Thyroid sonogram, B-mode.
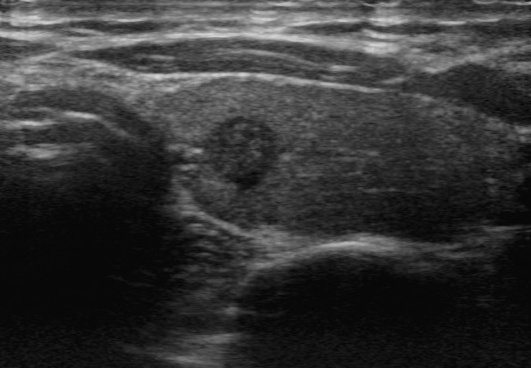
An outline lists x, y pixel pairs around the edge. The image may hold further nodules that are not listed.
The nodule is at [273, 128, 246, 109, 232, 105, 228, 109, 231, 114, 216, 121, 205, 134, 191, 139, 174, 137, 166, 141, 160, 160, 164, 171, 183, 189, 193, 193, 204, 181, 222, 186, 234, 184, 238, 192, 256, 190, 267, 179, 278, 174, 281, 159]. It was malignant on biopsy.